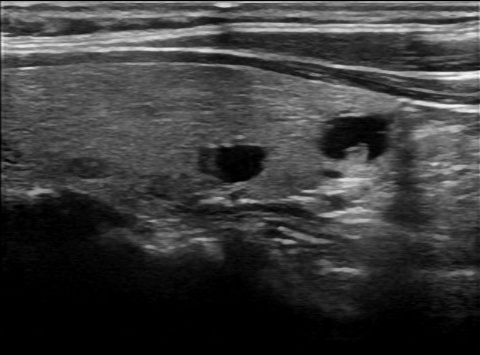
B-mode ultrasound of the thyroid.
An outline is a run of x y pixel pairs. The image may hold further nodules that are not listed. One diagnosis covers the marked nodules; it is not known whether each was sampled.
Ultrasound: Two nodules are marked, from left to right: 194 156 196 167 204 177 226 186 243 184 262 176 268 166 267 148 257 145 210 146 197 150; 390 117 374 114 338 115 323 121 317 132 320 155 331 161 361 161 387 152 391 144.
Diagnosis: benign, recorded for the image as a whole.